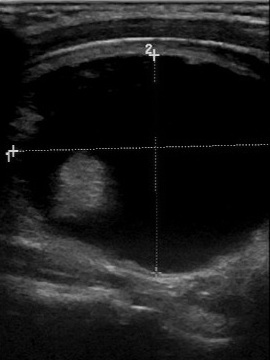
Grey-scale thyroid ultrasound image.
Calipers have been placed.
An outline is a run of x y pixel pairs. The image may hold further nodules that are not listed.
Ultrasound: A nodule is marked at 26 76 10 102 4 144 12 190 44 234 152 277 210 272 262 235 270 219 270 80 228 64 155 50 96 54.
Biopsy: benign.